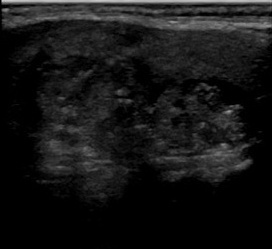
Thyroid sonogram, B-mode.
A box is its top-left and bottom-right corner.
A nodule is marked at (19, 38), (260, 184). Biopsy result: malignant.